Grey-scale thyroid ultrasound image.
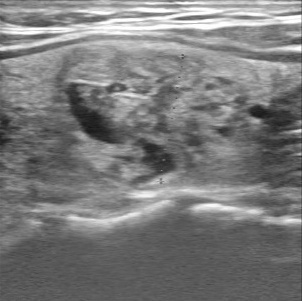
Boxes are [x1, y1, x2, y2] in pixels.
Location: [60, 52, 271, 186]
Cytology: benign